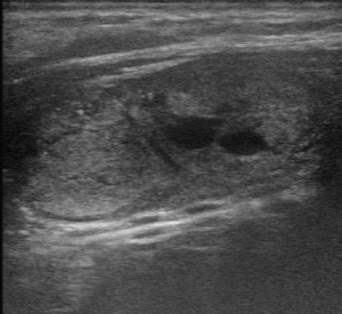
B-mode ultrasound of the thyroid.
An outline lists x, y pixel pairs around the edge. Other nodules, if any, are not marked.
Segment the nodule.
[150, 77, 138, 99, 149, 145, 172, 167, 212, 188, 242, 192, 272, 185, 293, 174, 317, 143, 320, 96, 310, 82, 281, 64, 257, 57, 215, 56, 168, 67]
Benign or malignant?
Needle biopsy: benign.